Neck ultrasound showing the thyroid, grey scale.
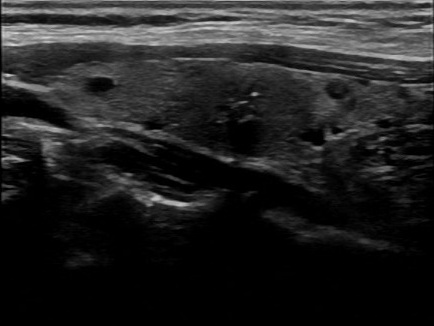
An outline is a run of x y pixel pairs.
Ultrasound: A focal thyroid nodule is seen at 141 123 144 128 158 130 224 159 308 165 313 150 303 137 314 122 318 93 283 64 232 59 193 62 175 71 157 111.
Biopsy: malignant.